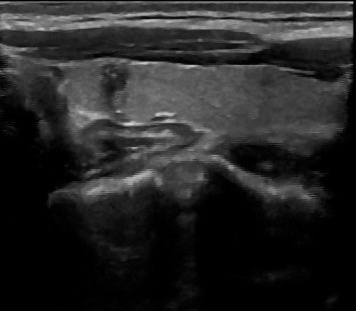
Thyroid sonogram, B-mode.
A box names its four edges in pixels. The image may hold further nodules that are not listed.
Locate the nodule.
left=93, top=61, right=129, bottom=94
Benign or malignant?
Recorded diagnosis: malignant.